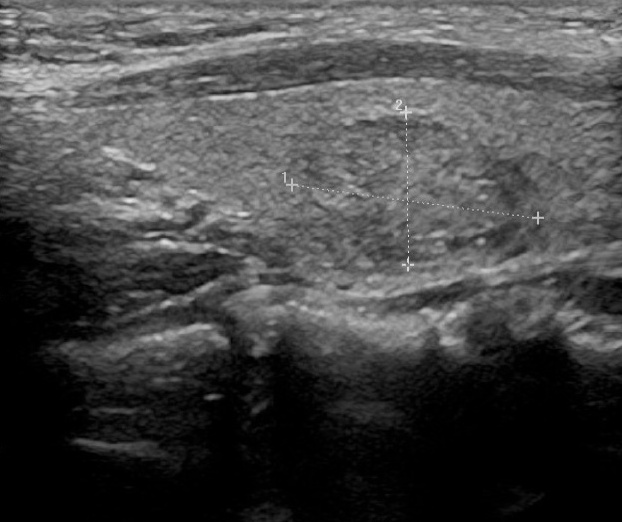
Still image from a thyroid ultrasound examination.
The image carries calipers.
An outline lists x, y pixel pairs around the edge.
Nodule: [536, 178, 496, 134, 453, 111, 321, 112, 288, 124, 279, 138, 282, 179, 306, 259, 327, 284, 355, 296, 405, 275, 483, 272, 542, 249, 549, 242, 548, 217]
Biopsy result: benign